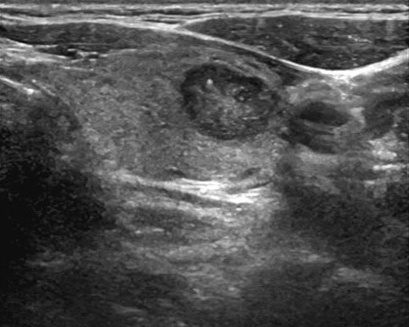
Grey-scale thyroid ultrasound image.
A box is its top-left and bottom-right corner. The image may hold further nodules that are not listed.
nodule: (175, 60), (281, 142)
biopsy: malignant